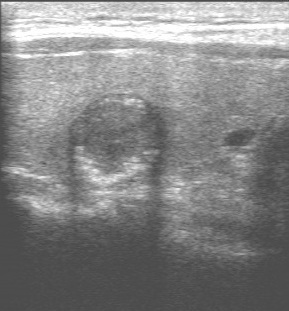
Still image from a thyroid ultrasound examination.
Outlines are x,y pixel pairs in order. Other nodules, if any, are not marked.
Ultrasound: A nodule is marked at [154,105,137,96,112,93,93,99,79,110,69,128,76,154,88,176,97,182,114,181,138,171,159,154,165,142,164,123].
Biopsy: malignant.